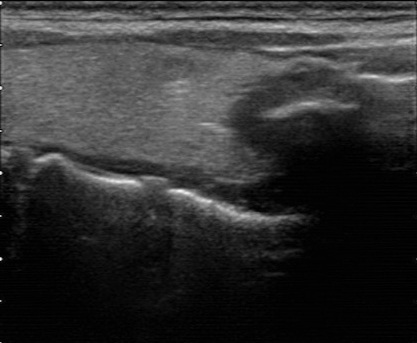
Neck ultrasound showing the thyroid, grey scale.
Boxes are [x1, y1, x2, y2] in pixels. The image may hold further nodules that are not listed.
{"nodules": [{"box": [224, 64, 368, 155]}], "biopsy": "malignant"}